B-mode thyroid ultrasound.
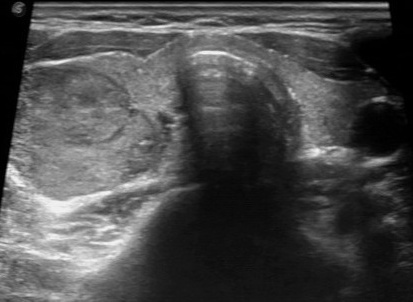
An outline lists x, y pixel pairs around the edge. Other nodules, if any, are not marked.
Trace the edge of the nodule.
[23, 70, 5, 159, 41, 194, 53, 201, 71, 201, 115, 191, 159, 170, 173, 139, 174, 124, 165, 111, 142, 109, 133, 103, 129, 86, 87, 67, 39, 63]
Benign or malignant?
Benign.